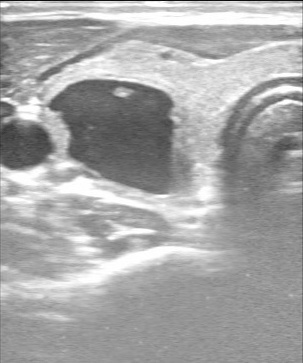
Neck ultrasound showing the thyroid, grey scale.
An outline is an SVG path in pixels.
There is a thyroid nodule at M46 100L51 129L67 159L108 182L151 196L177 200L191 198L197 192L205 167L199 131L187 107L166 92L131 79L92 76L65 84Z. It spans about half of the image width. Cytology from needle biopsy was benign.